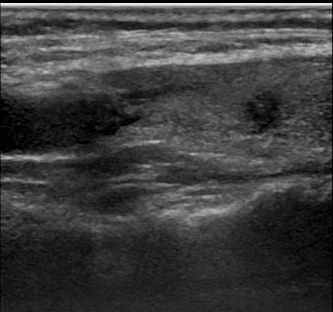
Thyroid sonogram, B-mode.
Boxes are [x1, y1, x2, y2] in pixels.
There is a thyroid nodule at [240, 83, 285, 136]. Malignant on needle biopsy.